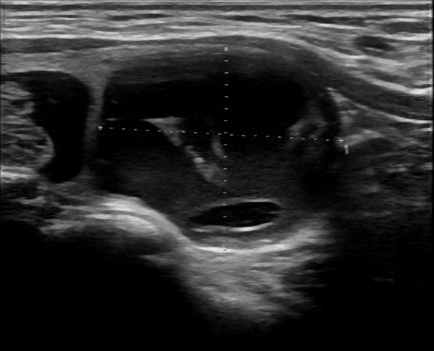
B-mode thyroid ultrasound.
Calipers have been placed.
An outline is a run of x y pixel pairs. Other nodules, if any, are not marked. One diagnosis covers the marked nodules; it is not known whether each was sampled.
One lobed outline is marked, which may hold touching nodules: 341 112 310 66 251 48 127 62 106 79 91 113 83 77 16 65 0 72 0 171 61 187 80 177 86 161 91 205 139 216 198 245 257 248 307 228 327 203 343 151. The diagnosis recorded for this image is benign.